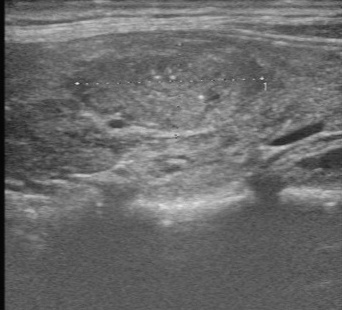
B-mode thyroid ultrasound.
The image carries calipers.
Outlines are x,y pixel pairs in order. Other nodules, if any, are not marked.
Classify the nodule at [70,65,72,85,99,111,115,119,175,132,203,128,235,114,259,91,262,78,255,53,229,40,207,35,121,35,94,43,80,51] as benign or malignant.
Cytology from needle biopsy was benign.